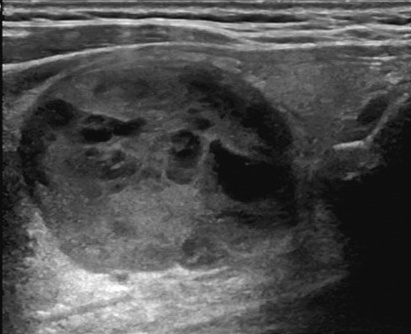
B-mode thyroid ultrasound.
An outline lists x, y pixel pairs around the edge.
A nodule is marked at [25, 113, 19, 159, 26, 196, 64, 258, 85, 271, 135, 277, 204, 269, 270, 250, 292, 235, 299, 198, 294, 140, 272, 96, 246, 77, 197, 60, 85, 68, 55, 81]. It spans about two thirds of the image width. Needle biopsy: benign.